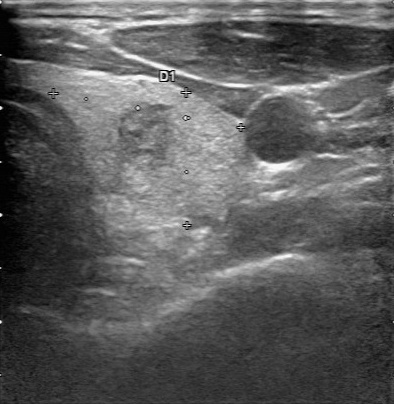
B-mode ultrasound of the thyroid.
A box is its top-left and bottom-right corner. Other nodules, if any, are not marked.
Thyroid nodule: (114, 100), (186, 178). It was malignant on biopsy.